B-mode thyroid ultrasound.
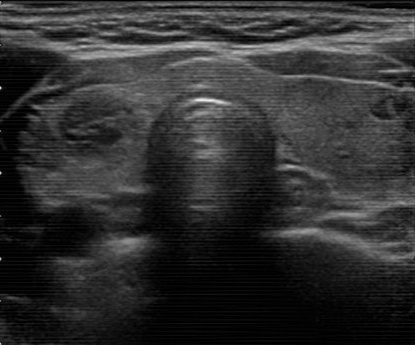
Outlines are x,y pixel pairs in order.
Ultrasound: A nodule is marked at [82,90,63,109,58,121,60,134,66,142,68,153,91,161,110,161,124,153,134,144,141,130,137,110,129,100,100,88]. It spans about a fifth of the image width.
Biopsy: benign.